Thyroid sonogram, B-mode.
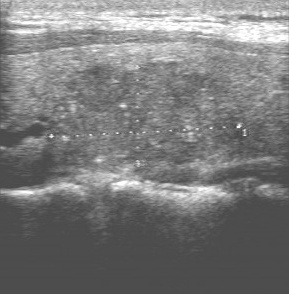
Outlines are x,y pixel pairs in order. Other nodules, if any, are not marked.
nodule: [248,102,239,85,169,53,148,57,135,68,93,56,69,72,52,101,45,130,50,170,70,176,115,175,125,170,247,163,251,147]
biopsy: malignant